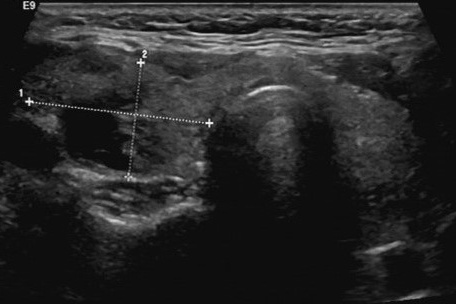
Grey-scale thyroid ultrasound image.
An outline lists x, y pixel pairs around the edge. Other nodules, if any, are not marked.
{"nodules": [{"outline": [17, 84, 15, 97, 21, 108, 57, 117, 60, 138, 73, 164, 112, 178, 142, 181, 188, 174, 209, 120, 201, 107, 197, 78, 152, 62, 87, 49, 55, 55]}], "biopsy": "benign"}